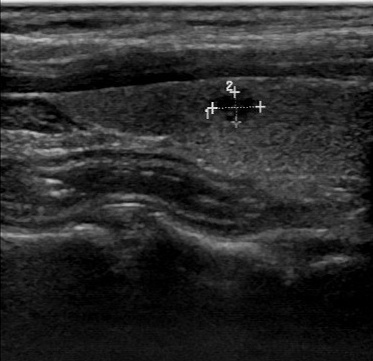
Grey-scale thyroid ultrasound image.
Calipers are visible.
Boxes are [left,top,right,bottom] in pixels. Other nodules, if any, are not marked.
Ultrasound: A focal thyroid nodule is seen at [207,84,256,123].
Biopsy: malignant.